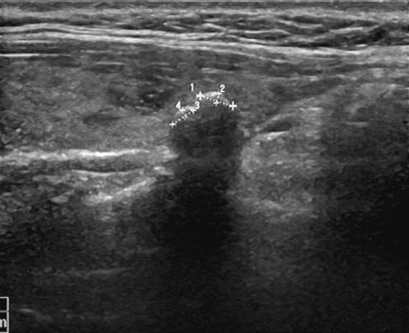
Still image from a thyroid ultrasound examination.
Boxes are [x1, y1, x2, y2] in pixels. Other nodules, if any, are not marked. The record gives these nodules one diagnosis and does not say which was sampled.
Two nodules are marked, from left to right: [135, 75, 171, 110]; [176, 83, 236, 123]. One diagnosis is recorded for this image: malignant.